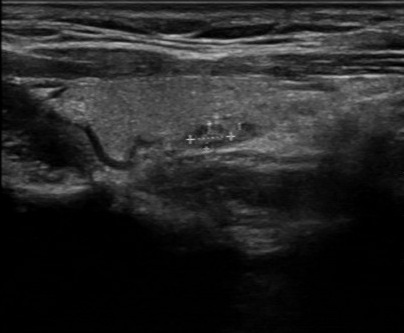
B-mode ultrasound of the thyroid.
Calipers have been placed.
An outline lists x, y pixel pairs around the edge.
Benign nodule: [184, 135, 189, 144, 203, 150, 218, 150, 225, 148, 231, 144, 234, 138, 230, 127, 222, 123, 209, 120, 201, 121, 187, 129].